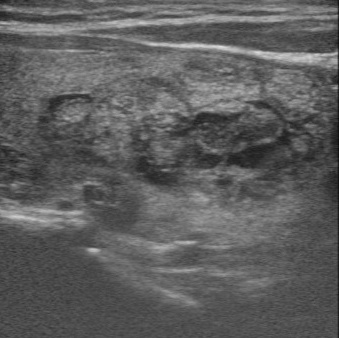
Grey-scale thyroid ultrasound image.
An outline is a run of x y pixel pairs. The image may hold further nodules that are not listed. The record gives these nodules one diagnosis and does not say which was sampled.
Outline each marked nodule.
Two nodules are marked, from left to right: 43 95 37 123 50 136 70 143 97 143 101 100 100 95 91 90 71 89; 319 82 281 61 188 66 167 72 139 91 128 129 129 158 147 181 171 187 233 187 298 158 314 142 324 97.
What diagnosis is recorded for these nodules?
The diagnosis recorded for this image is benign.